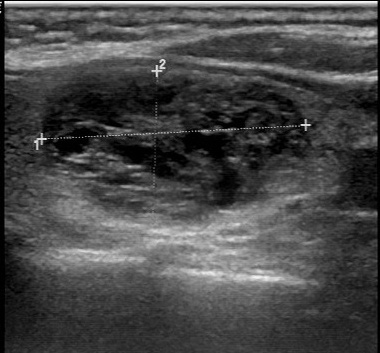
Still image from a thyroid ultrasound examination.
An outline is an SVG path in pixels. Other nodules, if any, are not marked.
A thyroid nodule, benign on biopsy, at M36 117L39 139L63 168L116 212L154 220L202 221L229 213L274 179L298 152L302 138L299 116L268 88L240 83L97 77L59 85Z. Its width is about two thirds of the image's.